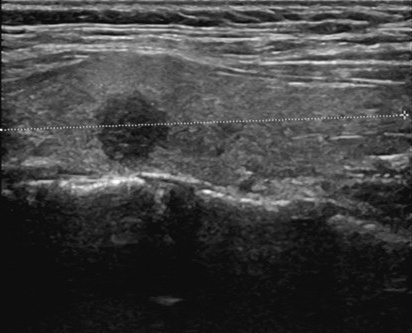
Thyroid sonogram, B-mode.
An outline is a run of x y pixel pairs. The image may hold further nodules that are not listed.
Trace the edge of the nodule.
151 99 135 92 117 94 105 103 95 114 94 135 96 143 110 159 128 161 147 156 160 149 165 139 167 124 164 114
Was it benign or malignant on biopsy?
Biopsy result: benign.